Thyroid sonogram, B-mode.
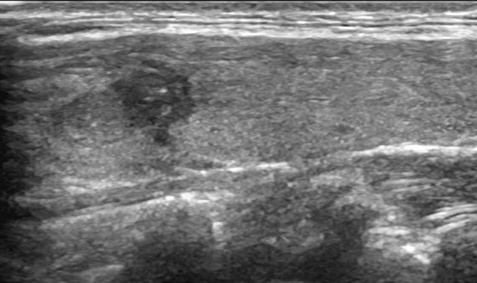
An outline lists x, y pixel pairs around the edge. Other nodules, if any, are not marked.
{"nodules": [{"outline": [142, 57, 133, 61, 116, 78, 104, 82, 116, 92, 115, 105, 123, 130, 130, 137, 140, 135, 143, 141, 151, 146, 169, 148, 177, 141, 169, 130, 188, 123, 197, 114, 199, 105, 194, 96, 194, 83, 174, 63]}], "biopsy": "malignant"}